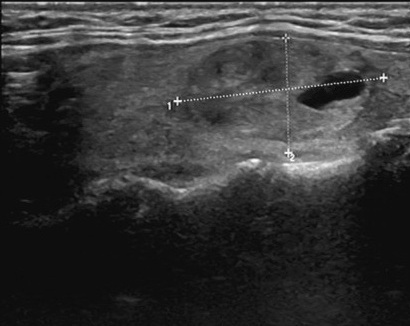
Grey-scale thyroid ultrasound image.
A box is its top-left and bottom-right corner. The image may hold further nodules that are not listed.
A nodule is marked at (176, 38), (376, 159). Biopsy result: benign.